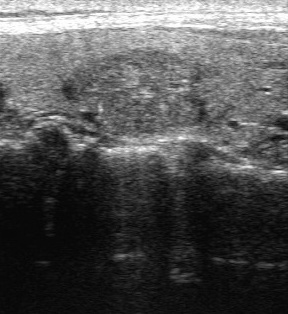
Thyroid sonogram, B-mode.
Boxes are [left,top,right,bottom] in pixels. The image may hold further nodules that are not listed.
There is a thyroid nodule at [59,44,221,138]. Needle biopsy: benign.